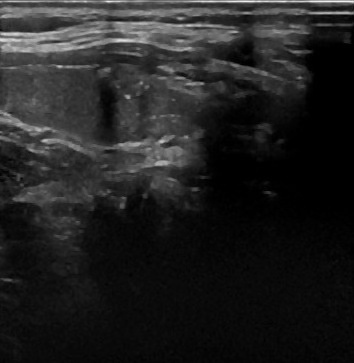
B-mode ultrasound of the thyroid.
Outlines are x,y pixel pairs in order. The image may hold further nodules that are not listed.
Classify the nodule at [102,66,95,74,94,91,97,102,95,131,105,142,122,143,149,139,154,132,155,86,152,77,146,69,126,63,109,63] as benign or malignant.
It was benign on biopsy.